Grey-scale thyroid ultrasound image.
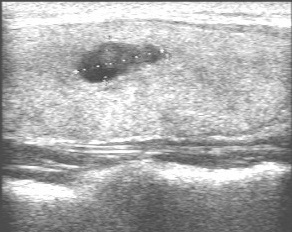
Calipers have been placed.
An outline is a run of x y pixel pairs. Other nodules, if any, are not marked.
Ultrasound: A focal thyroid nodule is seen at 72 67 80 84 96 86 137 76 159 65 164 52 157 46 146 43 101 39 80 49 74 59. It spans about a third of the image width.
Biopsy: benign.